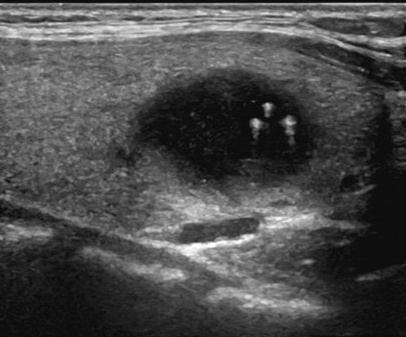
Still image from a thyroid ultrasound examination.
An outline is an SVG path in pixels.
nodule: M321 130L310 111L253 70L179 78L155 89L130 113L123 129L106 146L105 157L120 172L154 173L225 204L249 207L308 173L321 150Z
biopsy: benign